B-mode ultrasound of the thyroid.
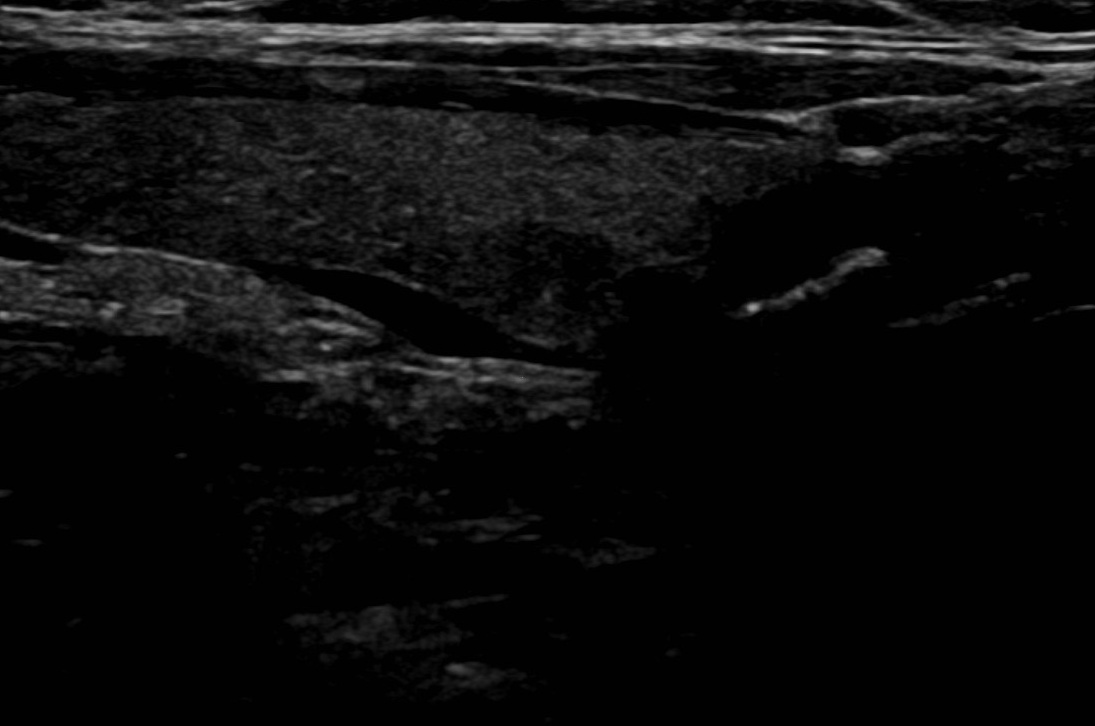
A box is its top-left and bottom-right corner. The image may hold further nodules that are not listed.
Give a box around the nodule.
(468, 215), (621, 305)
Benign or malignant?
It was malignant on biopsy.